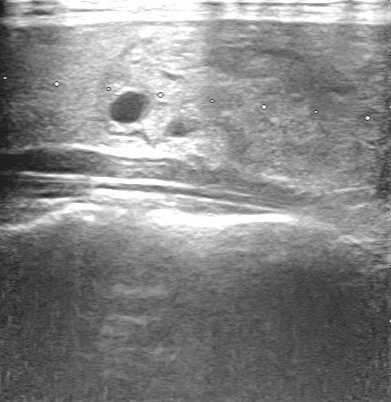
Grey-scale thyroid ultrasound image.
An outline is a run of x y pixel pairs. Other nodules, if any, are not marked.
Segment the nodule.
99 80 99 108 117 128 242 182 305 197 354 198 372 189 383 171 382 132 346 86 283 51 197 35 141 38 125 45
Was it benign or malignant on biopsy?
Benign.